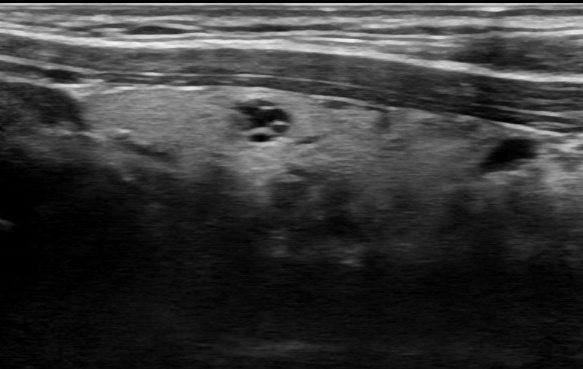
B-mode thyroid ultrasound.
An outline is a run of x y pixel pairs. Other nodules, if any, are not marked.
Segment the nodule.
230 110 232 119 240 133 254 140 270 142 286 132 290 125 288 112 281 104 272 100 248 99 238 103
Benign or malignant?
Recorded diagnosis: malignant.